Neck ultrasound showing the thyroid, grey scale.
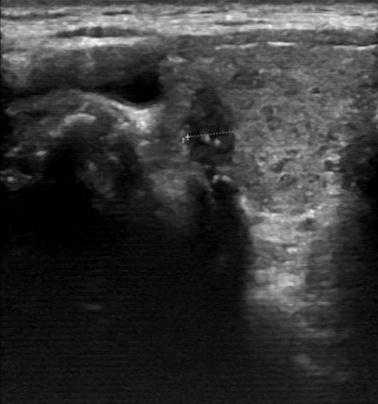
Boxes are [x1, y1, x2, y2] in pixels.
Biopsy-proven malignant nodule at [178, 81, 245, 186].